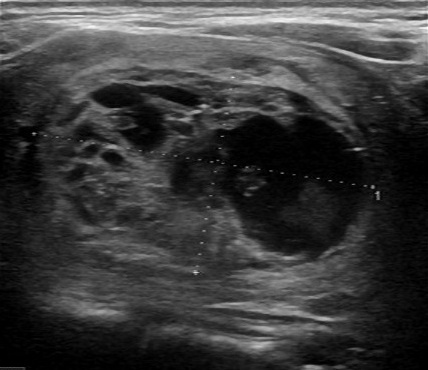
B-mode ultrasound of the thyroid.
Calipers have been placed.
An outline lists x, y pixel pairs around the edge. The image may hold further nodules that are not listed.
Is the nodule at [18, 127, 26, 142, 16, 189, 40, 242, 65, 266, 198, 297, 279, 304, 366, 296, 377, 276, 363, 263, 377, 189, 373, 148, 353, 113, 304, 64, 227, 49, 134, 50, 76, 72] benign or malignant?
Benign on needle biopsy.